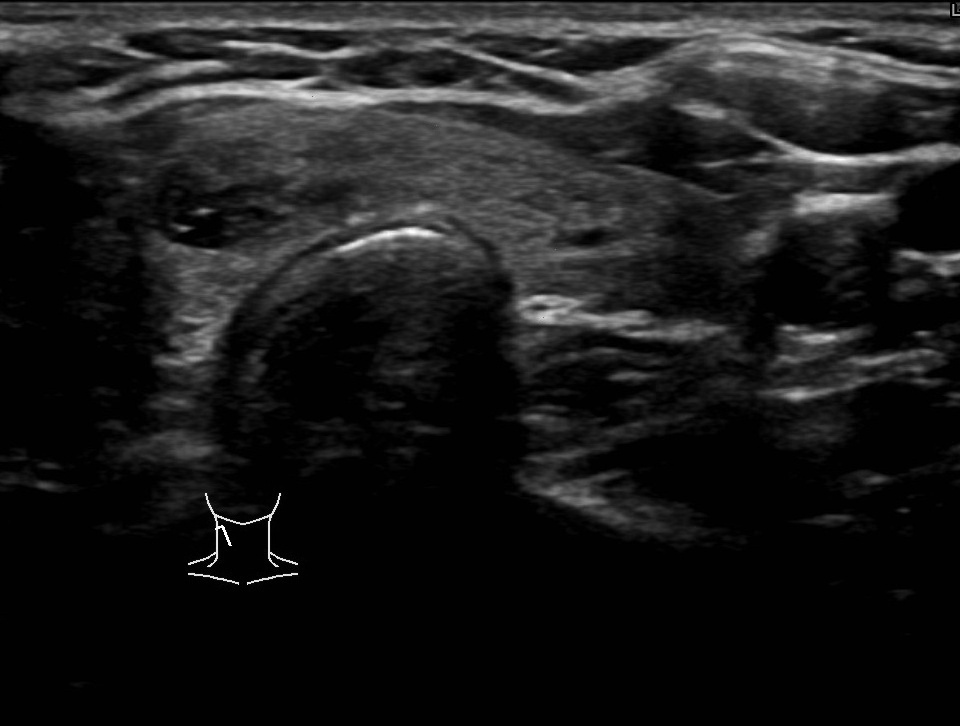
B-mode ultrasound of the thyroid.
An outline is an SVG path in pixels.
Thyroid nodule: M437 138L430 125L363 105L329 123L263 119L248 135L192 139L153 185L151 226L165 243L233 253L324 229H360L418 198Z. Its width is about a third of the image's. It was benign on biopsy.